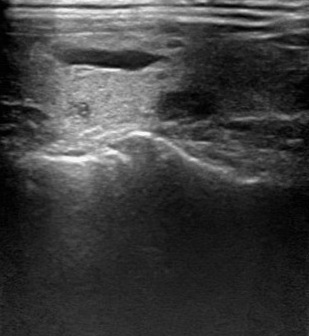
B-mode thyroid ultrasound.
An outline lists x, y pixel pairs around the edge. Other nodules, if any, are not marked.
{"nodules": [{"outline": [194, 45, 181, 59, 179, 73, 159, 95, 156, 129, 184, 151, 220, 167, 272, 178, 309, 178, 309, 52, 232, 41]}], "biopsy": "benign"}